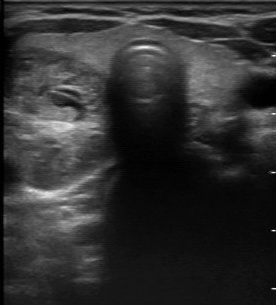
B-mode thyroid ultrasound.
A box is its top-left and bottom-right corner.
There is a thyroid nodule at (3, 48), (108, 125). It was benign on biopsy.